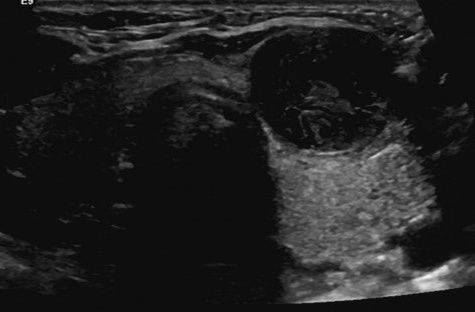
Thyroid sonogram, B-mode.
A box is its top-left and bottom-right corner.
A nodule is marked at (245, 25), (394, 159). Its width is about a third of the image's. Benign on needle biopsy.